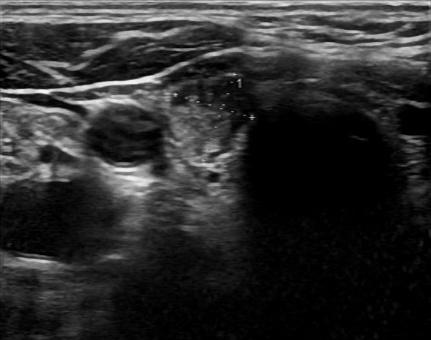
Thyroid sonogram, B-mode.
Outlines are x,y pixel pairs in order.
The nodule is at [244,74,234,71,222,75,193,76,174,82,161,90,157,106,167,119,167,128,183,147,187,161,214,164,219,155,229,152,239,134,253,120,259,108,258,95]. Cytology from needle biopsy was malignant.